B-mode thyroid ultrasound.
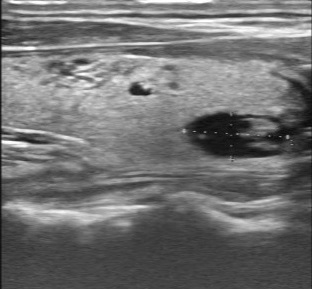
Calipers are visible.
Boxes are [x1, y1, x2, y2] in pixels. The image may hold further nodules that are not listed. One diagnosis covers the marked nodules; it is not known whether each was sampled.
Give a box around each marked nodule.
Two nodules are marked, from left to right: [3, 53, 194, 111]; [184, 102, 312, 162].
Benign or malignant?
One diagnosis is recorded for this image: benign.